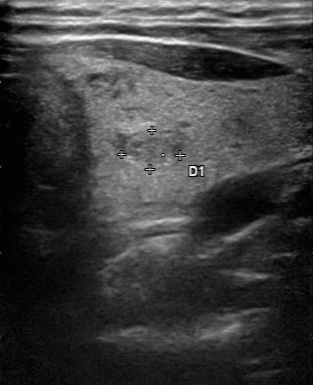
Neck ultrasound showing the thyroid, grey scale.
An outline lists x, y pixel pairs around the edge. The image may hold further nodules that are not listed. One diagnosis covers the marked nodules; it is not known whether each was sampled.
{"nodules": [{"outline": [87, 72, 86, 90, 92, 98, 105, 101, 128, 101, 133, 100, 140, 95, 143, 75, 139, 68, 127, 67, 120, 64, 101, 64, 89, 69]}, {"outline": [111, 138, 111, 146, 118, 151, 130, 165, 143, 172, 158, 174, 170, 169, 186, 156, 192, 142, 190, 135, 182, 129, 158, 128, 151, 125, 141, 126, 135, 129, 120, 130]}], "recorded_diagnosis": "benign"}